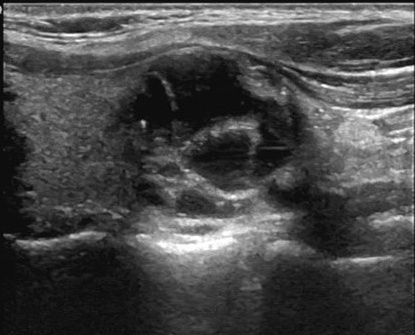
B-mode ultrasound of the thyroid.
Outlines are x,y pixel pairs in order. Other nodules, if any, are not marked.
Nodule: [109,111,104,135,126,169,138,205,172,218,209,220,278,209,313,192,348,118,289,72,247,54,201,44,153,57]
Biopsy result: benign